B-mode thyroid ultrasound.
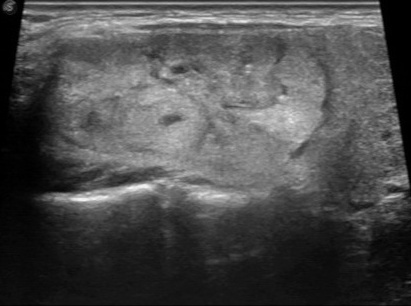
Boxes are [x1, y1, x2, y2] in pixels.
Nodule: [42, 34, 336, 191]
Biopsy result: benign